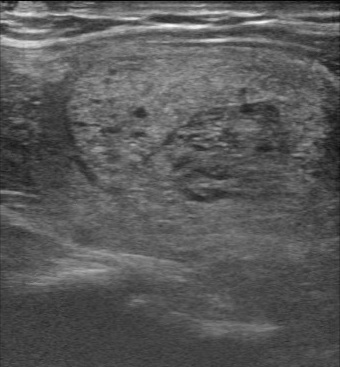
Neck ultrasound showing the thyroid, grey scale.
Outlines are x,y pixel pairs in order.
Thyroid nodule: [69,77,61,110,66,154,83,182,130,226,164,236,340,231,340,76,322,59,235,44,102,52]. It was benign on biopsy.